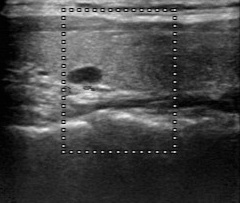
Ultrasound image of the thyroid gland.
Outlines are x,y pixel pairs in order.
Thyroid nodule: [64,74,66,81,84,87,99,87,104,79,103,72,96,64,91,63,73,65]. Cytology from needle biopsy was benign.